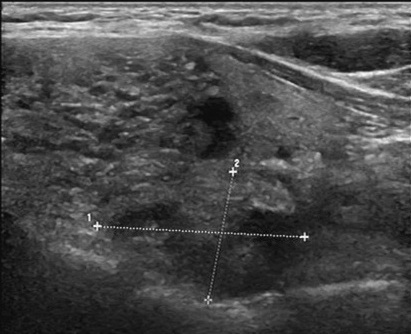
Thyroid sonogram, B-mode.
Calipers have been placed.
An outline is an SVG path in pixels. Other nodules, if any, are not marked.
Ultrasound: The nodule is at M18 49L11 60L10 134L95 204V230L113 262L216 309L282 292L311 266L315 233L292 232L263 211L241 162L236 104L203 51Z.
Biopsy: malignant.